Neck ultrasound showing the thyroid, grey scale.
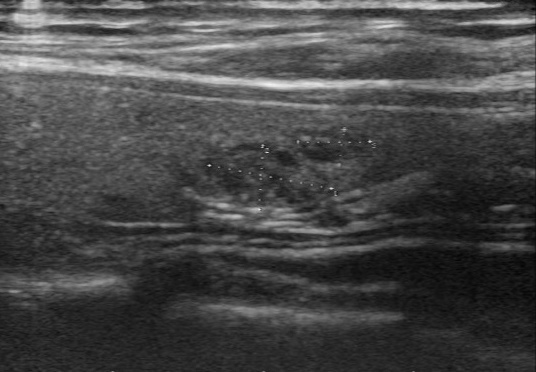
Calipers have been placed.
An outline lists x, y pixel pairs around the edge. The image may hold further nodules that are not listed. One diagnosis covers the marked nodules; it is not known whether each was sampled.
One lobed outline is marked, which may hold touching nodules: [378, 142, 367, 129, 339, 117, 313, 118, 291, 130, 290, 148, 250, 139, 226, 139, 213, 144, 204, 156, 200, 184, 211, 199, 231, 209, 254, 215, 305, 213, 336, 195, 332, 182, 308, 160, 340, 171, 360, 171, 377, 158]. The diagnosis recorded for this image is malignant.